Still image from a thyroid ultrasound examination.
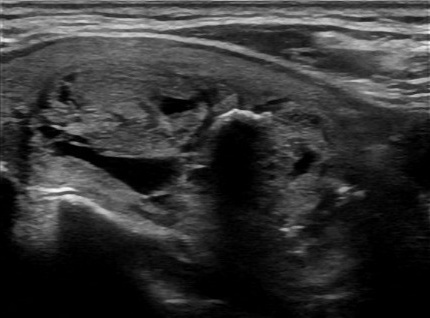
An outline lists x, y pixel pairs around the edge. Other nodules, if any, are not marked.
{"nodules": [{"outline": [0, 125, 0, 166, 20, 184, 74, 192, 134, 226, 253, 257, 312, 262, 346, 236, 369, 192, 337, 115, 316, 98, 236, 75, 188, 75, 124, 58, 72, 60, 18, 96]}], "biopsy": "benign"}